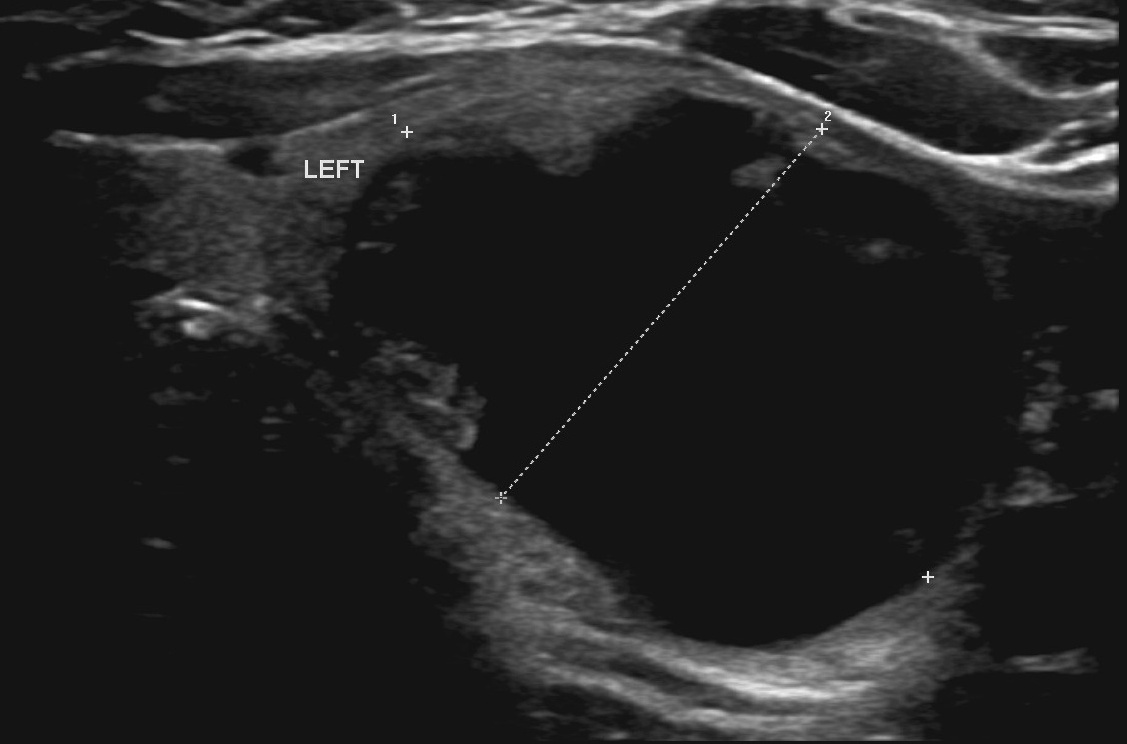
Thyroid sonogram, B-mode.
Calipers have been placed.
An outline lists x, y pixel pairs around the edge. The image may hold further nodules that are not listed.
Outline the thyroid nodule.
[325, 198, 307, 270, 344, 355, 526, 530, 672, 635, 734, 655, 844, 642, 986, 541, 1021, 432, 1010, 331, 978, 249, 873, 142, 725, 77, 542, 67, 429, 96]
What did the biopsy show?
Benign.